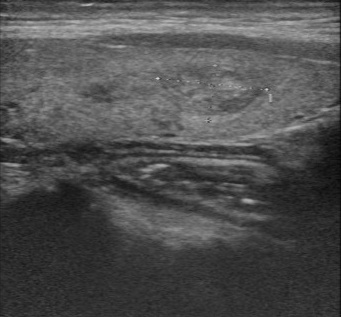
Still image from a thyroid ultrasound examination.
Calipers have been placed.
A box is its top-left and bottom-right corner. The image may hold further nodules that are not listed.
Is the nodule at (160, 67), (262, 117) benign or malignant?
Needle biopsy: benign.